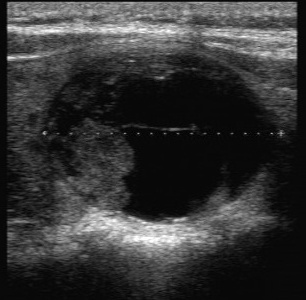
Grey-scale thyroid ultrasound image.
The image carries calipers.
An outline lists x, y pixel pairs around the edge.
Finding: A focal thyroid nodule is seen at [37, 116, 39, 144, 62, 179, 108, 212, 152, 220, 195, 221, 228, 208, 252, 188, 268, 150, 269, 114, 261, 98, 225, 62, 188, 49, 92, 52, 70, 68].
Biopsy outcome: benign.